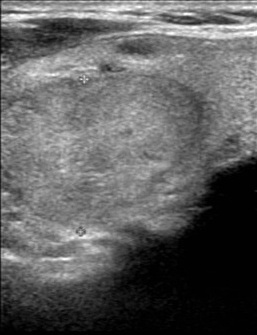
Grey-scale thyroid ultrasound image.
Calipers have been placed.
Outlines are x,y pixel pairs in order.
A nodule is marked at [211,92,113,56,99,56,89,70,15,86,4,93,0,105,0,189,35,218,58,222,83,236,111,233,163,193,207,145,219,115]. Biopsy result: benign.